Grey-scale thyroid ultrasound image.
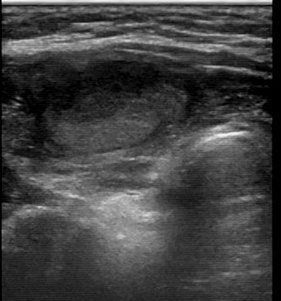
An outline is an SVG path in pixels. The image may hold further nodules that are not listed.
Biopsy-proven benign nodule at M23 93V111L32 127L44 139L77 151H102L146 140L168 129L189 108L188 88L175 75L150 65L80 64L52 69L31 78Z. Its width is about three fifths of the image's.